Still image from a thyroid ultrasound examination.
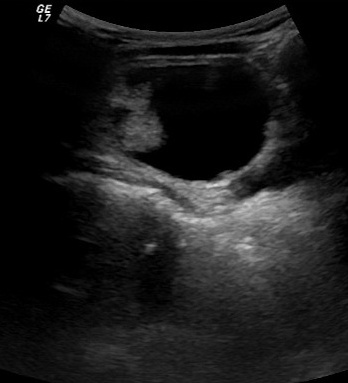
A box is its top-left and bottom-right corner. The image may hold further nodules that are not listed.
Nodule: (103, 52), (282, 186)
Biopsy result: benign